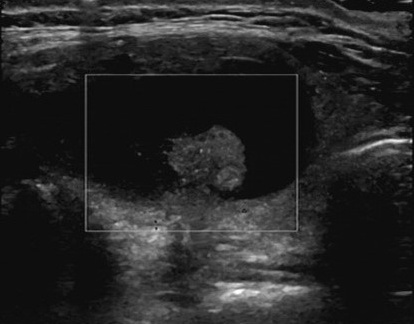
Still image from a thyroid ultrasound examination.
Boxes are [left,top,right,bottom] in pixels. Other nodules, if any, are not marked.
Findings: The nodule is at [53,47,318,224]. It spans about two thirds of the image width.
Cytology: benign.